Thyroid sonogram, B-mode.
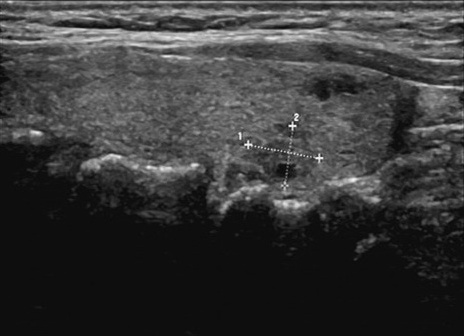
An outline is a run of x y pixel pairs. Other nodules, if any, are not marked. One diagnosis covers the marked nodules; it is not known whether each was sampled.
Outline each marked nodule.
Two nodules are marked, from left to right: 295 124 265 127 253 136 246 146 246 154 250 167 260 177 282 188 296 187 306 182 321 167 321 155 317 138 308 130; 364 79 351 72 329 73 314 80 311 83 309 90 311 94 317 98 340 99 350 96 360 90 363 86.
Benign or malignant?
The diagnosis recorded for this image is benign.